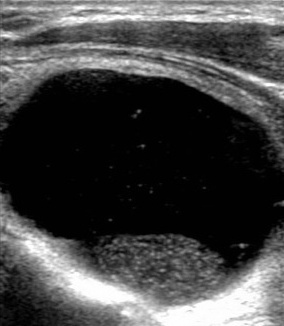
Neck ultrasound showing the thyroid, grey scale.
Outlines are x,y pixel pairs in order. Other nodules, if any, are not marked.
Ultrasound: A focal thyroid nodule is seen at [4,101,3,211,79,277,150,311,174,314,233,293,282,253,284,130,228,85,140,62,93,61,33,77].
Biopsy: benign.